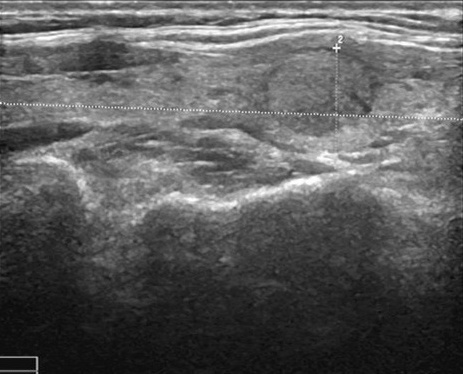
Still image from a thyroid ultrasound examination.
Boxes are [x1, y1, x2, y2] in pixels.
Findings: A focal thyroid nodule is seen at [261, 48, 382, 135].
Cytology: malignant.